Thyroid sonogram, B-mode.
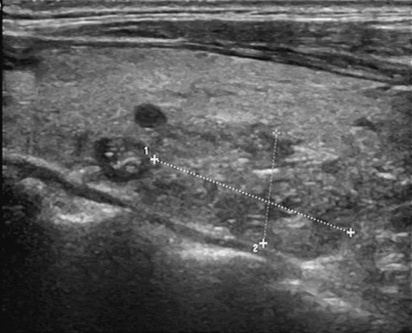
Calipers are visible.
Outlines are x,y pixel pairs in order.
Ultrasound: A focal thyroid nodule is seen at [97,145,103,169,116,180,194,208,256,246,306,254,332,249,353,232,358,173,349,150,335,132,308,120,204,101,156,102,122,114].
Biopsy: benign.